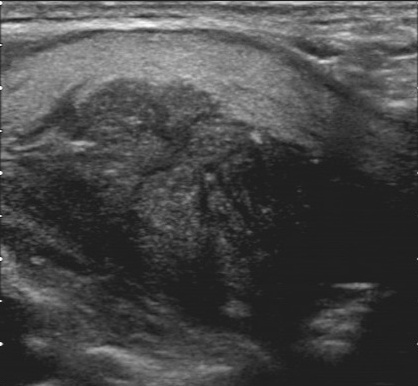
B-mode thyroid ultrasound.
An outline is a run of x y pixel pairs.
There is a thyroid nodule at 0 121 0 255 101 349 168 364 257 365 316 346 418 282 418 157 362 160 296 126 247 124 185 80 81 77 36 110. Malignant on needle biopsy.